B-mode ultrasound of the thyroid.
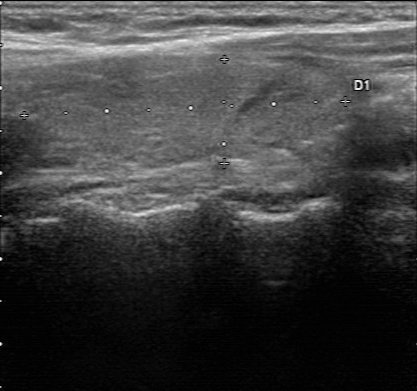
The image carries calipers.
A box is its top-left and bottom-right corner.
Finding: A focal thyroid nodule is seen at (239, 78), (347, 149).
Biopsy outcome: benign.